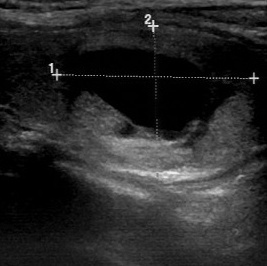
Grey-scale thyroid ultrasound image.
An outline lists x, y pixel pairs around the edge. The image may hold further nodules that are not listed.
{"nodules": [{"outline": [50, 78, 57, 116, 83, 141, 126, 170, 159, 180, 210, 179, 261, 153, 267, 122, 262, 89, 232, 55, 202, 38, 152, 27, 114, 26, 73, 46]}], "biopsy": "benign"}